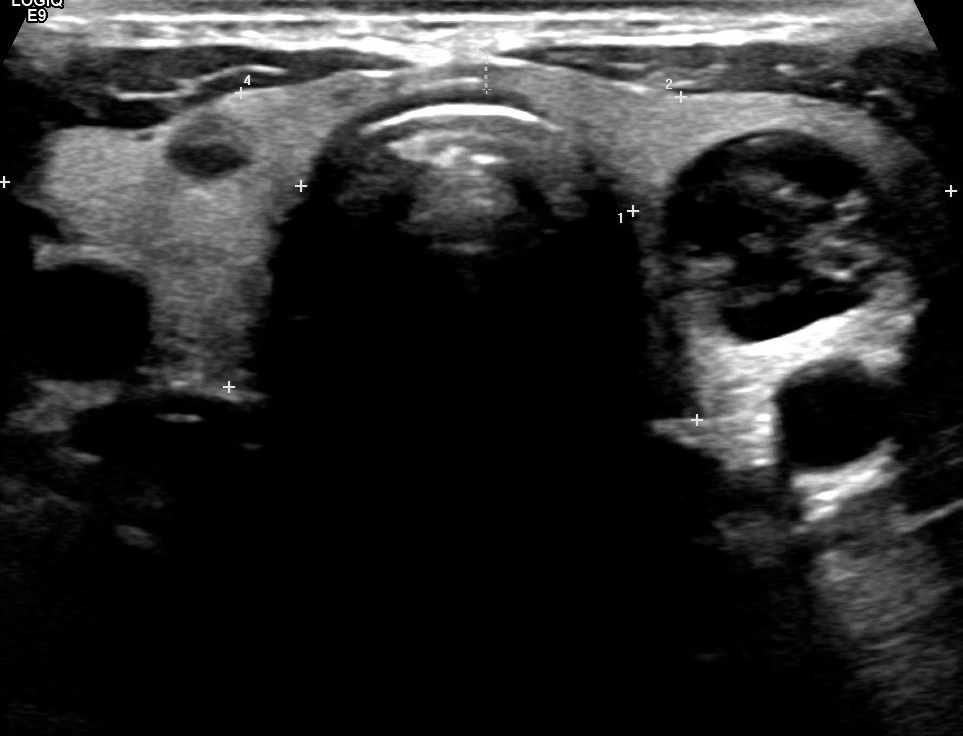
Thyroid sonogram, B-mode.
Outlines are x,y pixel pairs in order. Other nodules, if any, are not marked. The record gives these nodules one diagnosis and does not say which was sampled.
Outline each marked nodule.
Two nodules are marked, from left to right: [164,135,161,151,169,167,202,187,255,166,261,147,259,130,219,111,199,111,187,116]; [649,205,645,224,660,299,696,334,737,345,768,341,832,315,890,309,917,298,913,267,880,186,859,157,823,136,766,125,712,140,680,161].
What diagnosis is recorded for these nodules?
The diagnosis recorded for this image is benign.